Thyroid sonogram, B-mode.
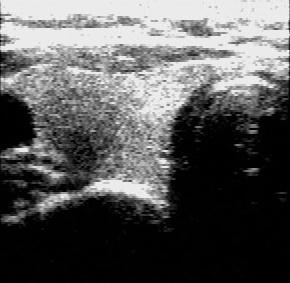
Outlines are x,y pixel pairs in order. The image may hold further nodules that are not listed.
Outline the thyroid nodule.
[54,109,47,119,45,134,48,145,62,161,106,178,123,172,122,144,119,125,114,115,92,105,84,104,68,105]
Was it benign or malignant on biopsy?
Malignant.